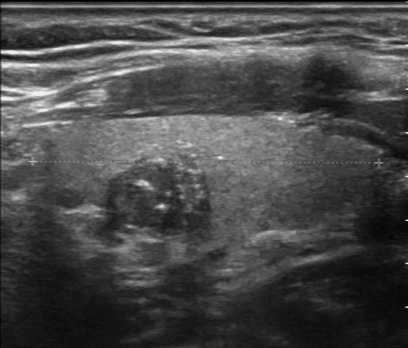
Grey-scale thyroid ultrasound image.
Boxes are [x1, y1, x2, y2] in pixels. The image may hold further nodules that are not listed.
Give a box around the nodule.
[80, 153, 211, 249]
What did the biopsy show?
Malignant.